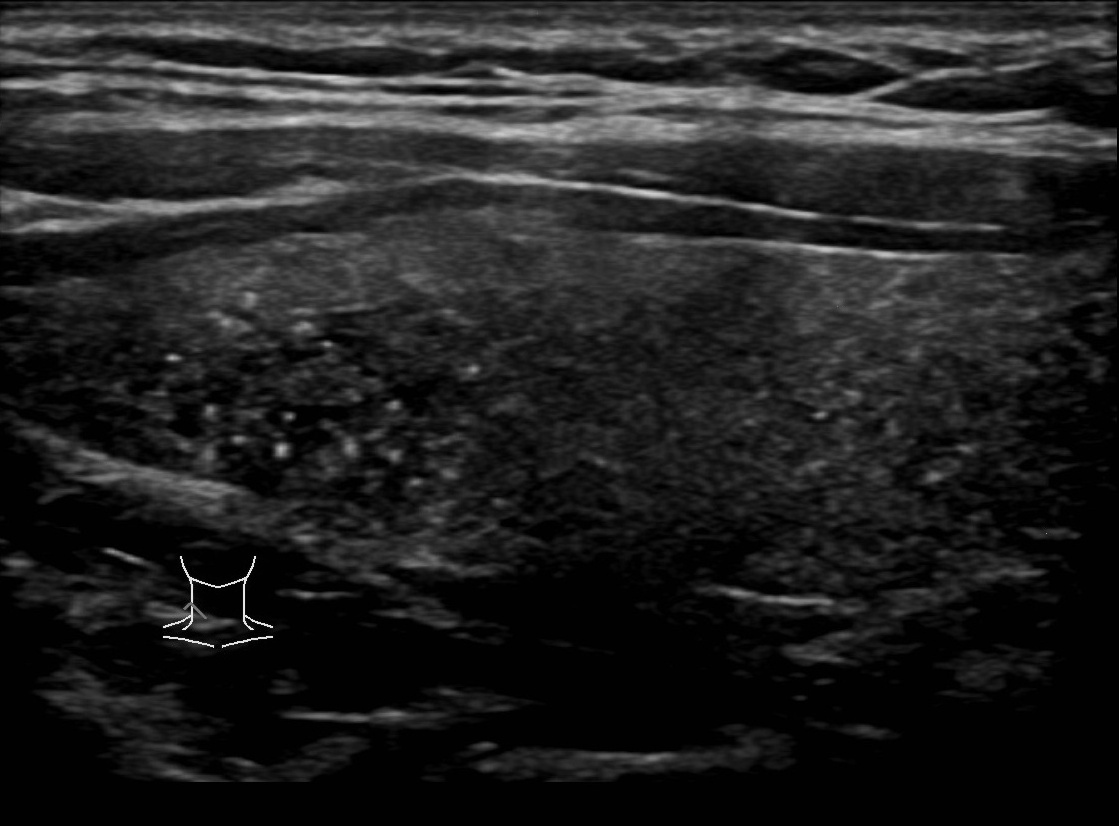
Still image from a thyroid ultrasound examination.
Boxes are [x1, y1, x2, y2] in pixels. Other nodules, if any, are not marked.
{"nodules": [{"box": [118, 301, 455, 536]}], "biopsy": "malignant"}